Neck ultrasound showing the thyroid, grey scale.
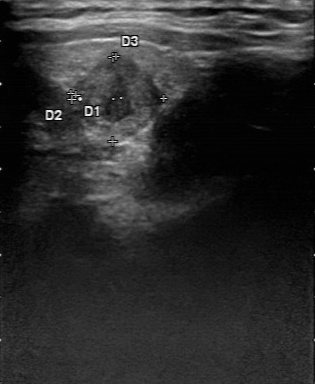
Calipers are visible.
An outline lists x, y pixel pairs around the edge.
Nodule: [118, 46, 96, 58, 72, 55, 66, 62, 70, 73, 62, 81, 39, 79, 43, 96, 77, 136, 112, 151, 154, 129, 165, 114, 170, 99, 158, 87, 154, 76, 134, 56, 122, 52]
Biopsy result: malignant